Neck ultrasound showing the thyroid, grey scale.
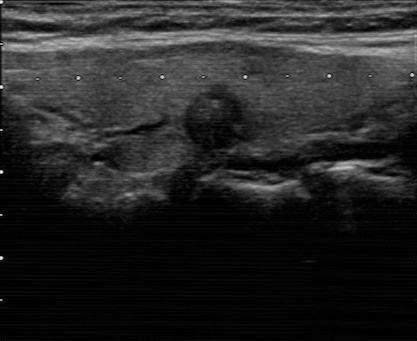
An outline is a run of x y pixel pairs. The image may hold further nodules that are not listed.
Findings: A focal thyroid nodule is seen at 224 80 210 83 192 94 186 102 180 118 182 130 188 143 206 159 224 159 232 156 242 144 255 139 256 129 250 118 246 102 229 90 229 82.
Cytology: malignant.